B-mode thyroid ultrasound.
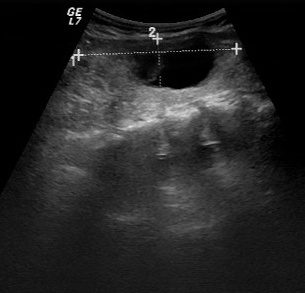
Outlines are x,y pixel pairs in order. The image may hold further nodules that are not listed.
Biopsy-proven benign nodule at [130,44,129,59,133,76,154,86,171,89,193,89,210,80,220,67,219,45,216,37,209,33,168,33,138,39].